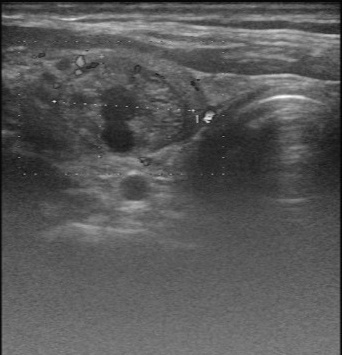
Ultrasound image of the thyroid gland.
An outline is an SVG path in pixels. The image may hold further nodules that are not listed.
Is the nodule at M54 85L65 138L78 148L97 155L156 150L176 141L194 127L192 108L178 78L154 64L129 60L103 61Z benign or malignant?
It was benign on biopsy.